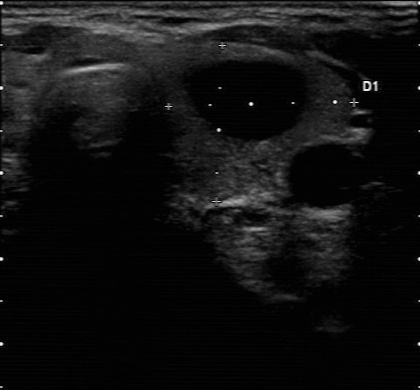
Thyroid sonogram, B-mode.
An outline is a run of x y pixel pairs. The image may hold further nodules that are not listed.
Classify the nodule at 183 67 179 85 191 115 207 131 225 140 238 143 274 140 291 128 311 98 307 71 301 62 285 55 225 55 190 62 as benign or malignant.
Cytology from needle biopsy was benign.